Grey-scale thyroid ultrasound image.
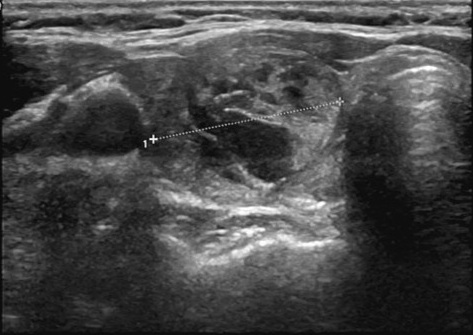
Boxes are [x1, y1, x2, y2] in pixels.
Location: [153, 45, 335, 180]
Cytology: benign